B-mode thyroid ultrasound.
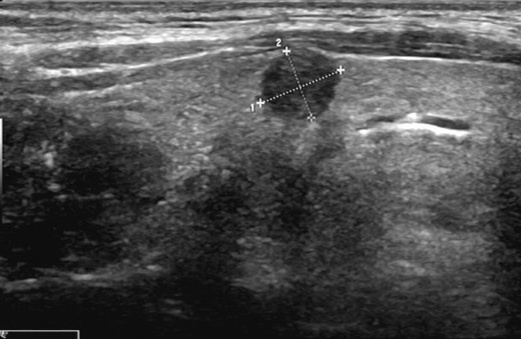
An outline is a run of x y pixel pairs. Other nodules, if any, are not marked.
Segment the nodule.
290 48 280 53 267 66 262 83 263 102 280 118 299 122 314 121 329 110 336 100 342 85 341 67 334 57 324 51 308 47
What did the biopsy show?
Malignant.